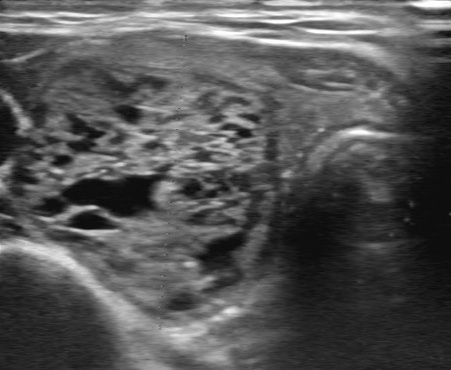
B-mode thyroid ultrasound.
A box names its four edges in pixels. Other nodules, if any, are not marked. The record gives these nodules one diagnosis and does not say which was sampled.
nodule 1: left=3, top=52, right=309, bottom=332
nodule 2: left=268, top=52, right=392, bottom=108
diagnosis: benign (for the image as a whole)